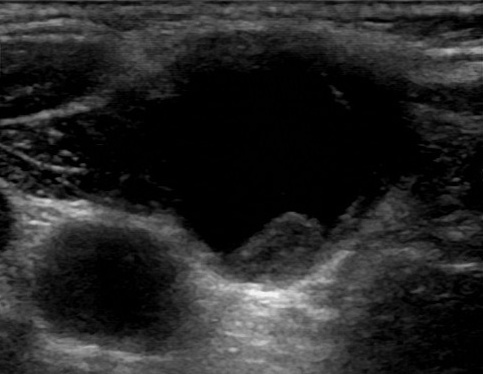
Grey-scale thyroid ultrasound image.
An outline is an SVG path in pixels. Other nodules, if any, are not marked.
The nodule is at M426 123L399 78L365 55L299 30L209 32L177 44L93 107L10 129L5 175L25 193L158 214L232 277L296 286L397 198Z. Cytology from needle biopsy was benign.